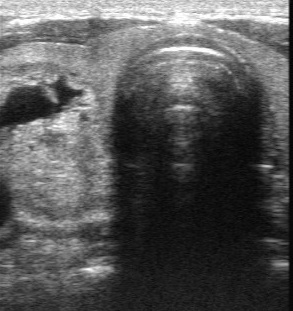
Neck ultrasound showing the thyroid, grey scale.
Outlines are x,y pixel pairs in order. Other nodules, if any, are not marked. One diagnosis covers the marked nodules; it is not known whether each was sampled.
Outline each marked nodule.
Two nodules are marked, from left to right: [12,78,5,120,7,136,39,139,84,131,103,108,106,96,89,81,68,74,60,64,32,64]; [101,153,87,141,28,148,8,184,17,221,37,227,67,226,89,220,110,209,111,172].
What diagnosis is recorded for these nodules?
The diagnosis recorded for this image is benign.